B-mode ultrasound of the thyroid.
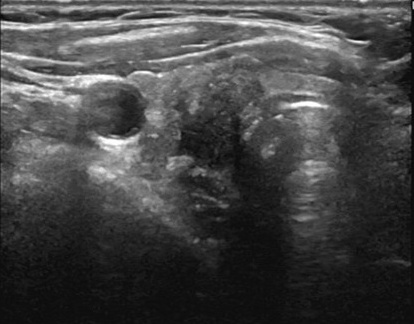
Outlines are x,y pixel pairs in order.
Finding: Thyroid nodule: [261,74,242,72,221,80,187,85,176,91,170,103,173,123,167,176,190,218,201,229,228,227,242,201,235,177,244,109,259,101]. Its width is about a quarter of the image's.
Biopsy outcome: malignant.